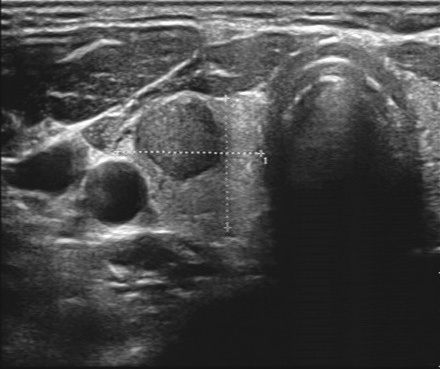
Grey-scale thyroid ultrasound image.
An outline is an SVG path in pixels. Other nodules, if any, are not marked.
Thyroid nodule: M138 107L129 135L131 149L155 163L172 182L187 183L213 171L221 173L230 171L234 135L228 122L216 119L207 100L188 92H179L150 99Z. It spans about a quarter of the image width. Needle biopsy: malignant.